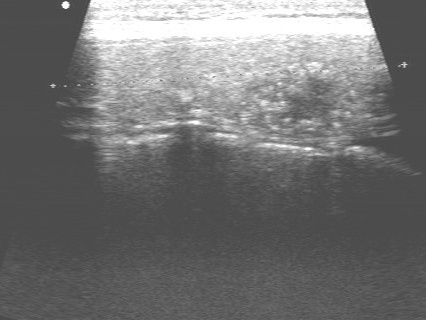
Grey-scale thyroid ultrasound image.
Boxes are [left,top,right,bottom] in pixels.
There is a thyroid nodule at [237,55,362,152]. Malignant on needle biopsy.